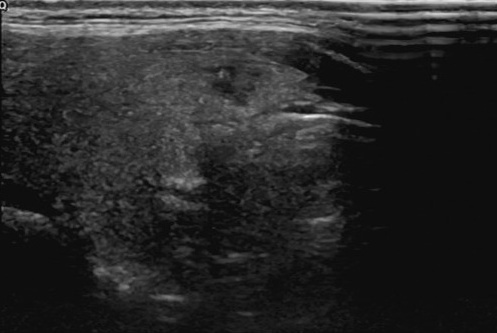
Thyroid sonogram, B-mode.
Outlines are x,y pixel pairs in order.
There is a thyroid nodule at [191,63,192,71,209,92,226,105,238,108,252,107,255,102,255,96,263,87,267,70,255,61,242,56,226,56]. Biopsy result: malignant.